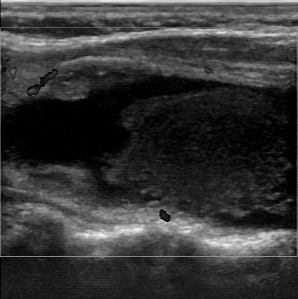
Ultrasound image of the thyroid gland.
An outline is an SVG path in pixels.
Finding: A nodule is marked at M8 106L4 142L14 164L86 198L120 208L162 206L238 232H277L295 223L297 106L280 86L90 61L29 85Z.
Biopsy outcome: benign.